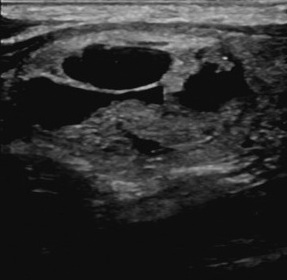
B-mode ultrasound of the thyroid.
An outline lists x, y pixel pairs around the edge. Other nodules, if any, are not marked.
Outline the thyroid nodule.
[11, 81, 14, 112, 29, 131, 136, 170, 167, 167, 216, 147, 241, 122, 254, 90, 251, 73, 235, 46, 148, 26, 112, 26, 58, 41, 26, 58]
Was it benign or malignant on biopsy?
Benign on needle biopsy.